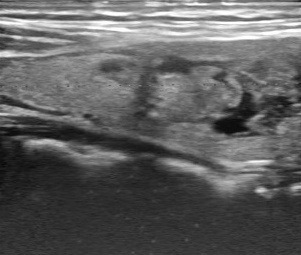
Neck ultrasound showing the thyroid, grey scale.
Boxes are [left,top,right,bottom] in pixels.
Finding: The nodule is at [132,52,301,142].
Biopsy outcome: benign.